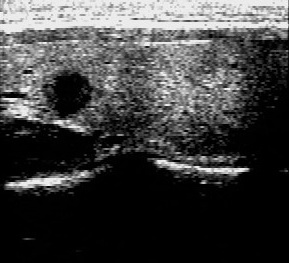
Neck ultrasound showing the thyroid, grey scale.
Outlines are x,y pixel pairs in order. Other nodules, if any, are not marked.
A thyroid nodule, malignant on biopsy, at [43,72,41,79,43,97,49,110,57,120,75,117,86,110,95,91,93,80,82,69,70,67,54,67]. It spans about a fifth of the image width.